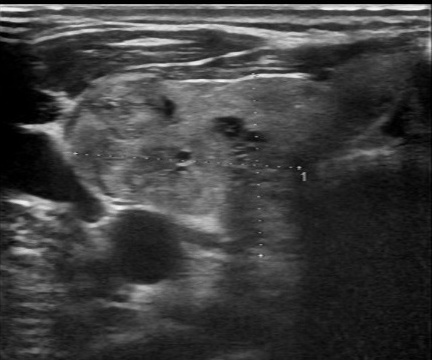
Neck ultrasound showing the thyroid, grey scale.
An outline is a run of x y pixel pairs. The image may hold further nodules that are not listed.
A thyroid nodule, benign on biopsy, at 65 136 80 182 99 196 187 217 210 214 231 202 256 176 271 149 271 137 263 127 229 109 187 106 160 91 134 84 92 96 69 124. It spans about half of the image width.